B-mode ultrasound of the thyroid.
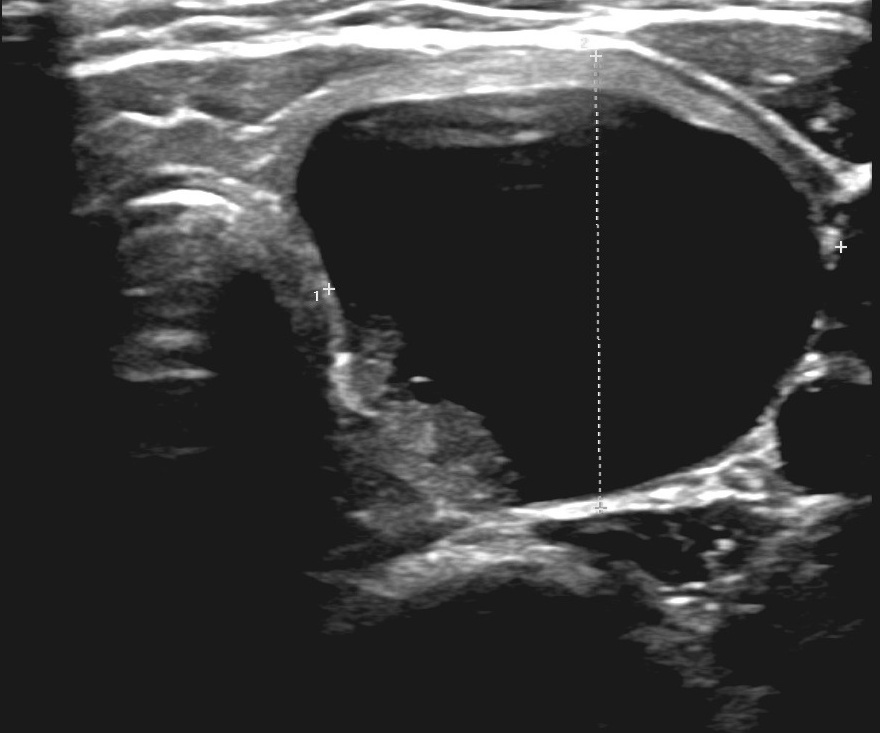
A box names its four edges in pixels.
nodule: left=290, top=83, right=837, bottom=508
biopsy: benign